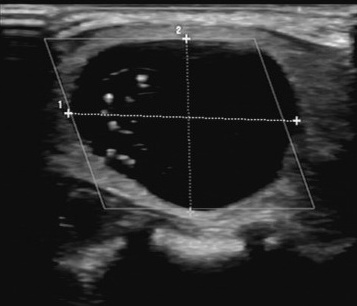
Thyroid ultrasound.
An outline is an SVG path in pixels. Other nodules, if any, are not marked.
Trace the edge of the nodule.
M80 69L68 97L70 128L112 170L177 206L205 211L251 197L275 184L297 147L296 89L269 50L190 36H143L95 50Z
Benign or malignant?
Benign.